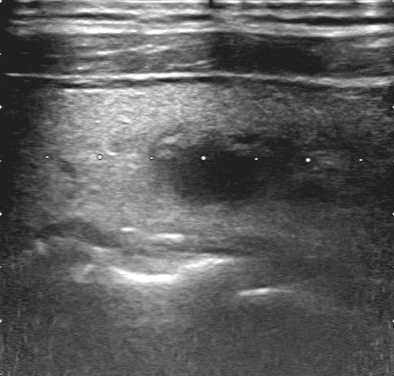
Grey-scale thyroid ultrasound image.
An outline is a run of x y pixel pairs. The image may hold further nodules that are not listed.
Location: 154 148 152 188 182 206 268 213 366 213 386 205 391 189 386 150 357 127 341 121 188 120 163 132
Cytology: benign